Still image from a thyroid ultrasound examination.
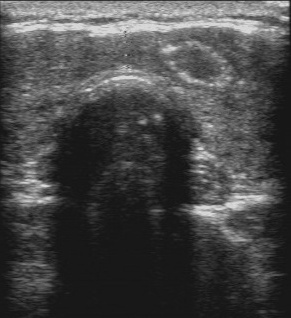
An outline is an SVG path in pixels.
Nodule: M156 48L157 56L160 60L193 88L202 91H213L237 87V76L233 63L224 57L213 45L192 36L180 37Z
Biopsy result: malignant